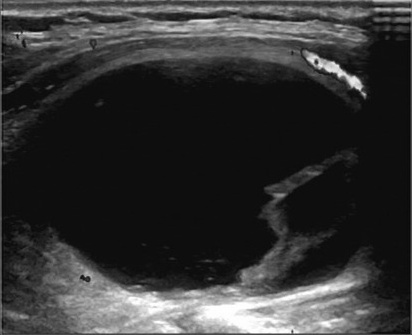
Thyroid ultrasound.
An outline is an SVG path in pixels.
Finding: The nodule is at M404 136L355 73L311 51L158 44L69 68L20 102L7 125L5 176L51 245L109 285L159 295L261 292L389 258L404 230Z.
Biopsy outcome: benign.